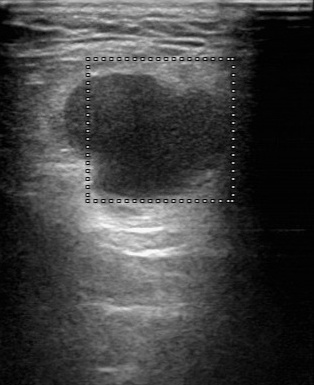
Still image from a thyroid ultrasound examination.
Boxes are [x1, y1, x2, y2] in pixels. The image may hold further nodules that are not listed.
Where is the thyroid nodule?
[48, 70, 236, 219]
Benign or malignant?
It was benign on biopsy.